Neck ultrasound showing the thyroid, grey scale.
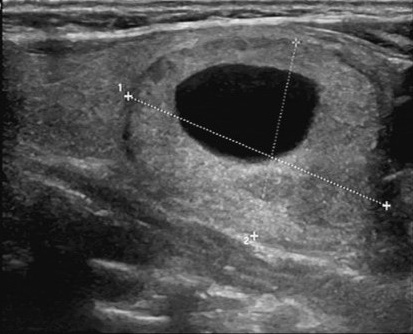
Calipers are visible.
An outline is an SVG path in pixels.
Finding: A nodule is marked at M135 74L119 110L134 195L240 240L311 260L340 261L376 239L369 165L380 145L376 78L346 49L303 35L234 29L178 46Z. Its width is about three fifths of the image's.
Biopsy outcome: benign.